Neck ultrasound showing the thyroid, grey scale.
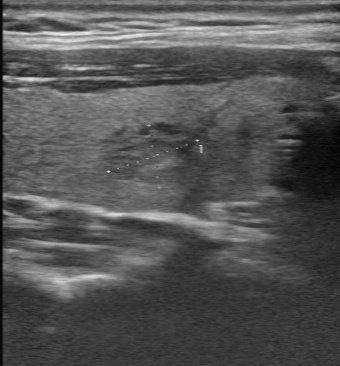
Calipers are visible.
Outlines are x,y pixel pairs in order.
A focal thyroid nodule is seen at [108,142,107,169,111,175,124,183,175,187,192,182,201,170,202,145,196,136,187,132,162,129,124,129,111,136]. Needle biopsy: benign.